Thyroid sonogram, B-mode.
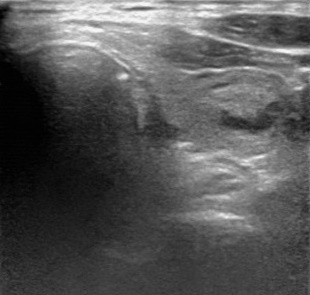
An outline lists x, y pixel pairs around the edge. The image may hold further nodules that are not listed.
{"nodules": [{"outline": [202, 89, 200, 112, 217, 127, 268, 132, 310, 150, 310, 82, 290, 92, 248, 79, 232, 80, 225, 84, 215, 83]}], "biopsy": "benign"}